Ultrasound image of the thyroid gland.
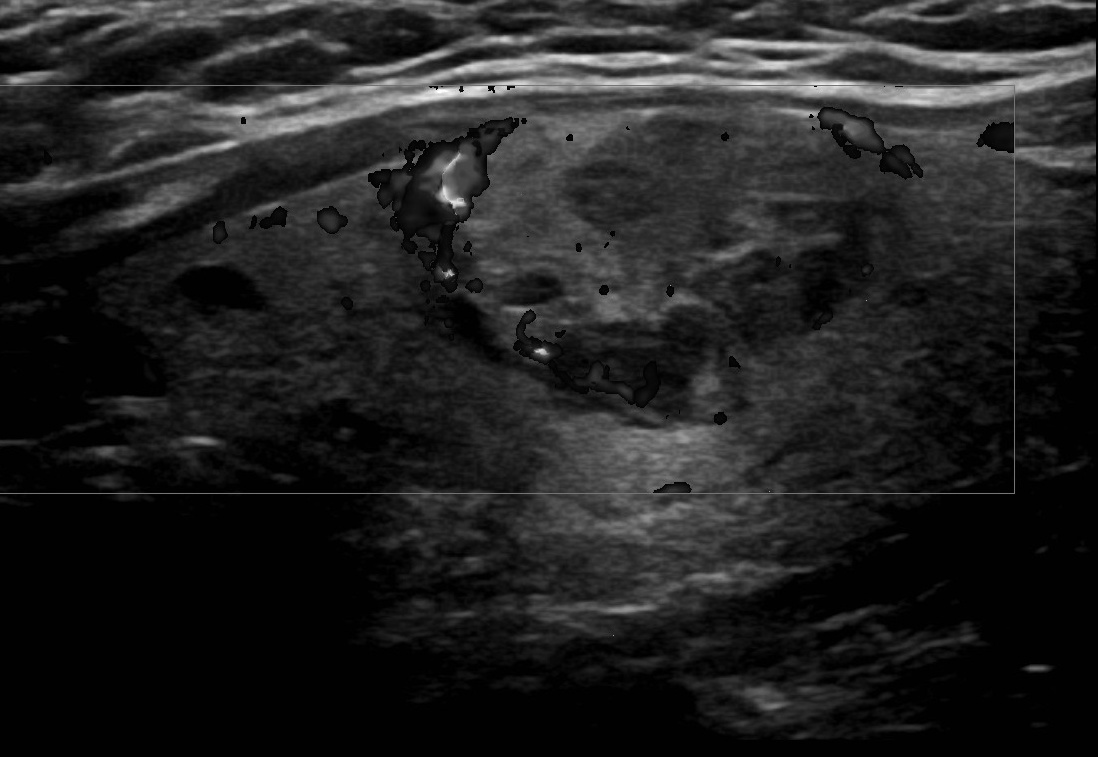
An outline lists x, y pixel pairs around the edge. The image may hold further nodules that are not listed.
{"nodules": [{"outline": [867, 150, 804, 116, 737, 104, 639, 103, 503, 121, 455, 145, 438, 171, 423, 223, 424, 281, 453, 334, 558, 416, 634, 432, 717, 425, 838, 336, 864, 298, 883, 221]}], "biopsy": "malignant"}